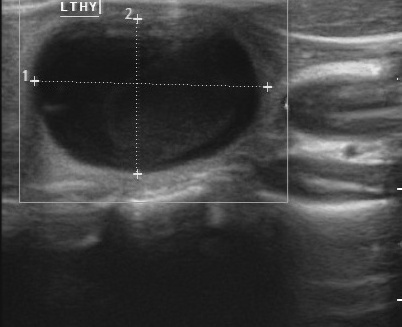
Still image from a thyroid ultrasound examination.
Calipers are visible.
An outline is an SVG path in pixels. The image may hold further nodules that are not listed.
A thyroid nodule, benign on biopsy, at M280 61L270 40L238 11L85 12L38 33L25 65L24 92L45 140L69 164L122 177H159L204 164L269 123L283 93Z.